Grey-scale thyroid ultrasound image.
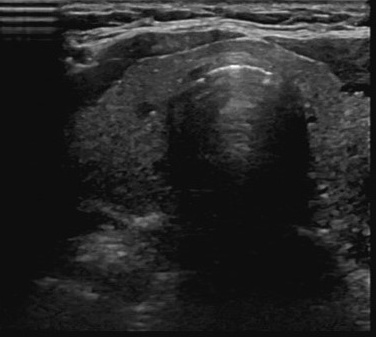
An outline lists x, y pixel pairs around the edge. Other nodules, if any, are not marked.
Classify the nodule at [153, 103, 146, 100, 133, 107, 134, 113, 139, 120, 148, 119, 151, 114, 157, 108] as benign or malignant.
It is recorded as benign.